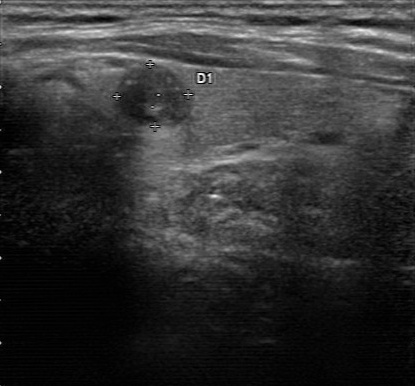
B-mode thyroid ultrasound.
Calipers have been placed.
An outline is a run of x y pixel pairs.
There is a thyroid nodule at 128 67 121 75 115 93 116 108 123 120 138 126 159 128 178 125 189 118 192 94 186 81 172 66 164 62 148 61. Malignant on needle biopsy.